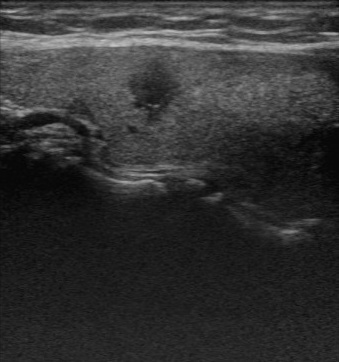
Grey-scale thyroid ultrasound image.
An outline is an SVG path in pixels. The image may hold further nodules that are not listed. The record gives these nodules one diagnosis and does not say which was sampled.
Finding: There are two marked nodules (left to right): M157 56L152 60L133 65L128 70L121 84L128 92L127 105L138 110L146 118L145 124L152 127L161 124L174 99L186 93V84Z; M126 122L123 132L131 136L141 135L142 131L139 126Z.
Diagnosis on record: malignant, recorded for the image as a whole.